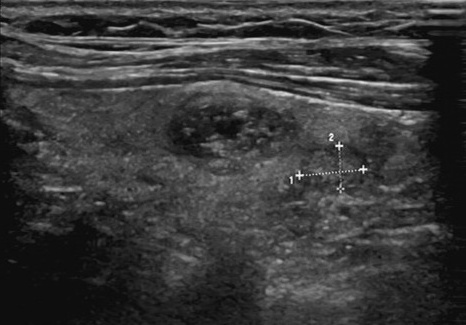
Grey-scale thyroid ultrasound image.
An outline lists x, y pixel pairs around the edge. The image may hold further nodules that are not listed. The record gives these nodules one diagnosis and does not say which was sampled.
Findings: There are two marked nodules (left to right): [165, 122, 164, 139, 177, 158, 213, 175, 235, 180, 256, 176, 280, 164, 292, 154, 298, 139, 298, 125, 293, 114, 283, 104, 256, 94, 196, 91, 180, 99]; [375, 161, 372, 155, 362, 147, 342, 139, 319, 141, 302, 149, 298, 161, 298, 176, 302, 184, 310, 188, 330, 193, 352, 194, 370, 185, 375, 175].
Recorded diagnosis: benign, recorded for the image as a whole.